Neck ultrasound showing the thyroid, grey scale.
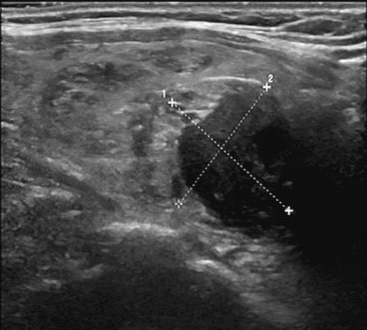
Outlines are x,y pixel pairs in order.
There is a thyroid nodule at [159,111,149,146,166,200,192,227,286,272,331,273,352,265,366,236,359,121,333,95,271,79,202,82]. Biopsy result: benign.